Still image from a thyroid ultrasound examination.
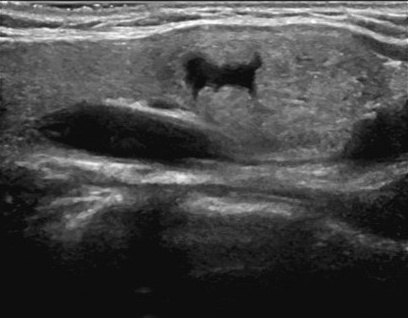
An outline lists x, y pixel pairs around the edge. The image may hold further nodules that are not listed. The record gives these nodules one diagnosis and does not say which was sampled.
{"nodules": [{"outline": [17, 135, 17, 143, 185, 173, 205, 173, 237, 159, 241, 148, 179, 103, 150, 97, 130, 101, 123, 96, 90, 96, 40, 108, 25, 117]}, {"outline": [185, 53, 182, 78, 192, 102, 199, 102, 200, 93, 204, 87, 208, 87, 213, 96, 228, 86, 245, 90, 255, 101, 260, 96, 257, 73, 265, 69, 266, 65, 261, 50, 256, 50, 250, 62, 233, 59, 219, 61, 193, 48], "may_hold_touching_nodules": true}], "recorded_diagnosis": "benign"}